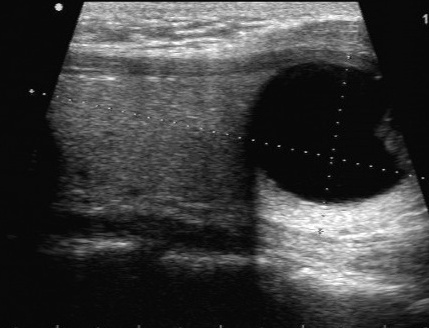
Grey-scale thyroid ultrasound image.
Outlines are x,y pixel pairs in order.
A focal thyroid nodule is seen at [258,82,244,109,240,152,250,170,291,198,327,207,380,201,413,181,424,153,421,115,413,94,400,79,360,65,316,58,280,60]. It was benign on biopsy.